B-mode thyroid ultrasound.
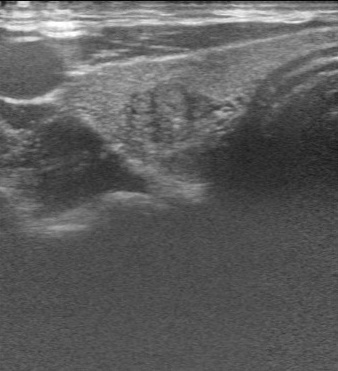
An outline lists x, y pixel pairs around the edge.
Finding: Thyroid nodule: [253, 91, 242, 89, 215, 99, 194, 88, 185, 77, 168, 75, 157, 78, 128, 94, 113, 109, 111, 134, 132, 155, 152, 162, 190, 150, 214, 137, 231, 124, 247, 104].
Biopsy outcome: malignant.